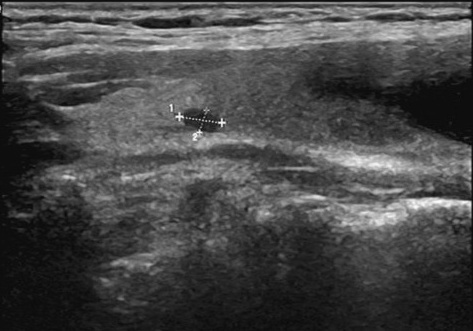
Thyroid sonogram, B-mode.
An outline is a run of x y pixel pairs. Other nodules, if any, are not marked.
Thyroid nodule: 178 116 183 126 195 132 218 133 221 125 216 115 203 106 185 107. It spans about a tenth of the image width. It is recorded as benign.